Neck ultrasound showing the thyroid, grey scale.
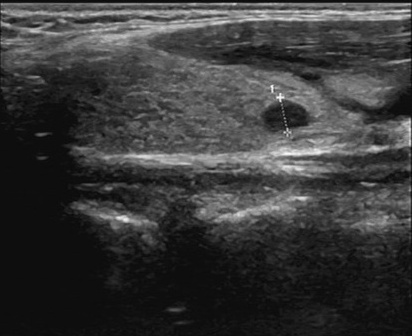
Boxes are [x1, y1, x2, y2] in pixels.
Findings: There is a thyroid nodule at [262, 98, 309, 132]. Its width is about an eighth of the image's.
Recorded diagnosis: benign.